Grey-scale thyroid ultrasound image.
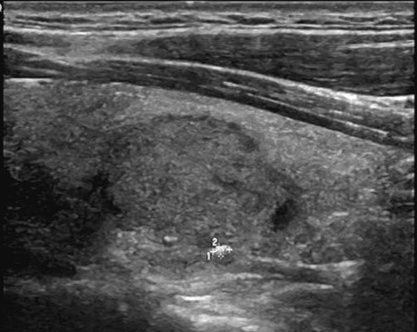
Calipers have been placed.
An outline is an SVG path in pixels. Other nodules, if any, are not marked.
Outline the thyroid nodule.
M94 142V209L122 257L151 279L200 282L242 273L250 261L286 258L309 220L311 197L285 165L268 158L267 139L212 111L124 114Z
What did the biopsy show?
It was benign on biopsy.